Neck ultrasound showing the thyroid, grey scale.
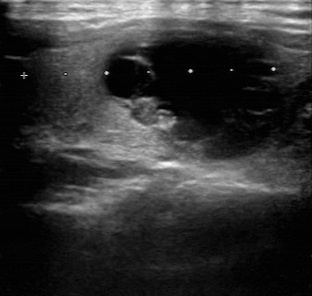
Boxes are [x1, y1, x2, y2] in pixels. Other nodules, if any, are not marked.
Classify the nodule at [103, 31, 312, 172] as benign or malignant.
Benign.